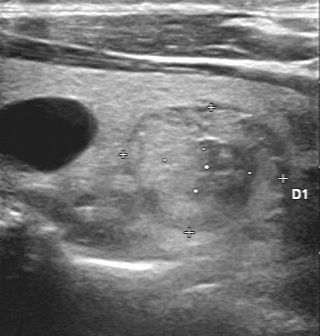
B-mode ultrasound of the thyroid.
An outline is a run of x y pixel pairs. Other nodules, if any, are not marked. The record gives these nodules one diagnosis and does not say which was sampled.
There are two marked nodules (left to right): 87 99 68 93 70 90 42 91 8 103 0 112 2 160 10 168 47 178 74 169 93 155 94 113; 129 131 124 160 160 219 226 234 265 225 285 197 286 164 270 126 239 106 179 102 148 111. One diagnosis is recorded for this image: benign.